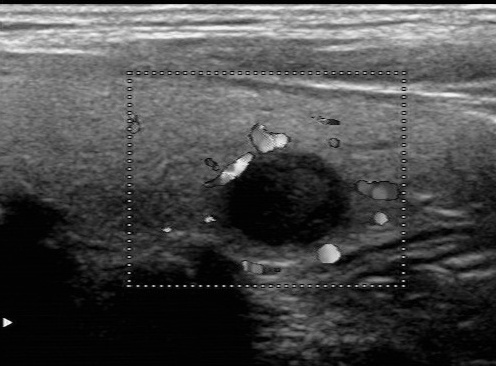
Still image from a thyroid ultrasound examination.
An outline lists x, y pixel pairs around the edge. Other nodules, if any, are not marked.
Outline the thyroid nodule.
[343, 182, 332, 168, 310, 153, 280, 151, 243, 156, 225, 163, 207, 178, 198, 194, 201, 221, 213, 236, 231, 245, 268, 247, 311, 243, 331, 232, 343, 217]
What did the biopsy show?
Benign.